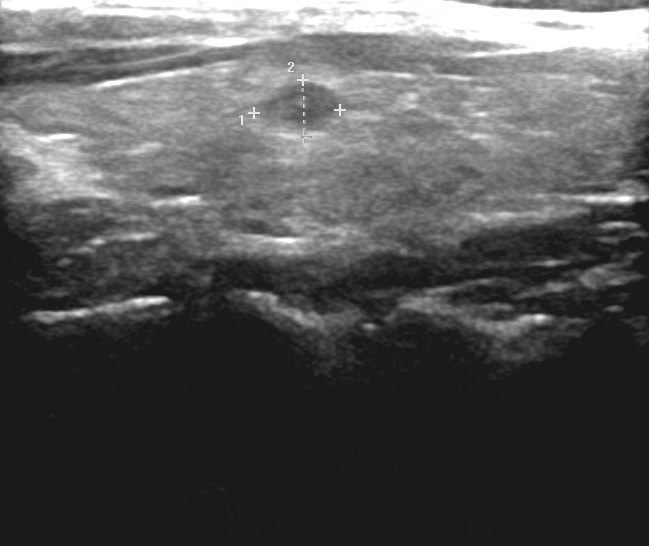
Grey-scale thyroid ultrasound image.
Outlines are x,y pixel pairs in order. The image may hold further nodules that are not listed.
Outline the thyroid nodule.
[344,106,340,95,329,86,321,82,304,80,287,85,264,96,255,106,253,115,278,128,293,129,308,133,320,130,337,120,344,112]
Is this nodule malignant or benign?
Malignant.